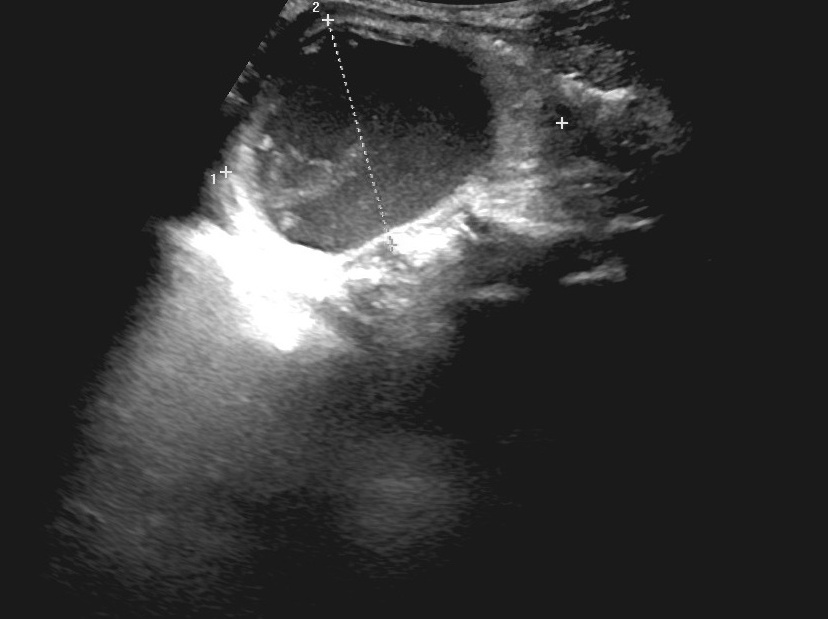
Thyroid sonogram, B-mode.
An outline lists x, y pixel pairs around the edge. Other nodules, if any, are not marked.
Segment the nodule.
[476, 51, 435, 34, 365, 24, 331, 25, 307, 36, 278, 62, 254, 110, 245, 158, 254, 208, 290, 241, 353, 250, 429, 215, 497, 167, 508, 141, 501, 79]
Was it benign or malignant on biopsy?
It was benign on biopsy.